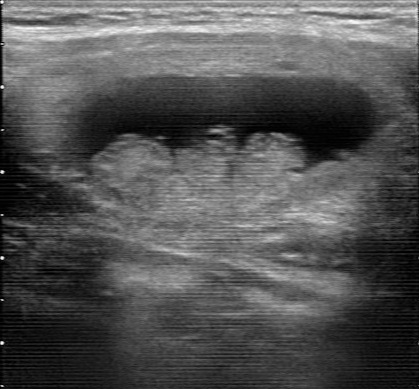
B-mode ultrasound of the thyroid.
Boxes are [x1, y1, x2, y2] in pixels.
Findings: A focal thyroid nodule is seen at [72, 74, 380, 223]. Its width is about three quarters of the image's.
Cytology: benign.